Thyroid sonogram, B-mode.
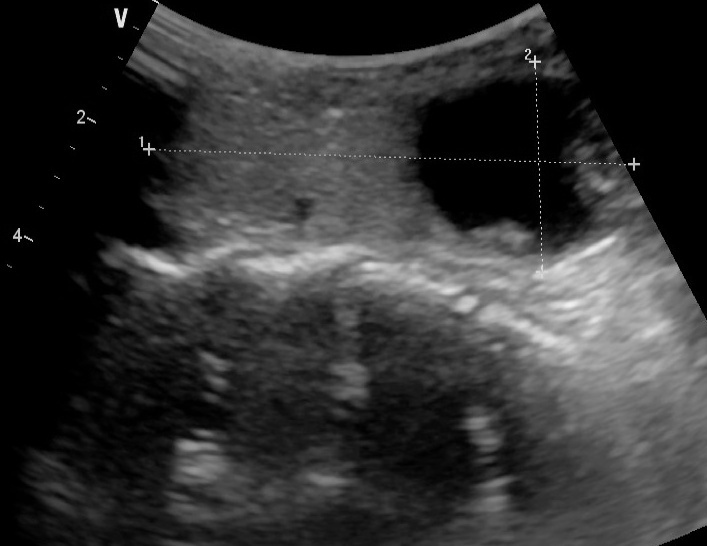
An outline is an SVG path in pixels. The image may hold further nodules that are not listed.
nodule: M575 57L537 49L498 54L419 80L395 98L392 136L404 194L422 231L450 254L477 265L549 268L616 236L641 214L646 184L630 119L616 89Z
biopsy: benign